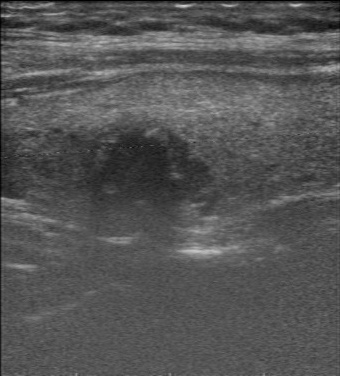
Neck ultrasound showing the thyroid, grey scale.
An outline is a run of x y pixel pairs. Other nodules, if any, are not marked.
Thyroid nodule: 0 142 3 198 10 206 70 232 160 234 202 218 211 201 213 187 203 157 169 131 150 125 49 121 17 126. Cytology from needle biopsy was malignant.